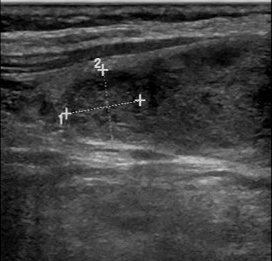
Grey-scale thyroid ultrasound image.
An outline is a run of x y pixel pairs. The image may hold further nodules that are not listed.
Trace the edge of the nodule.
61 93 58 106 63 116 78 131 108 141 126 139 136 133 145 121 147 106 138 80 121 73 105 69 84 74 72 81
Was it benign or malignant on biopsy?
Benign.